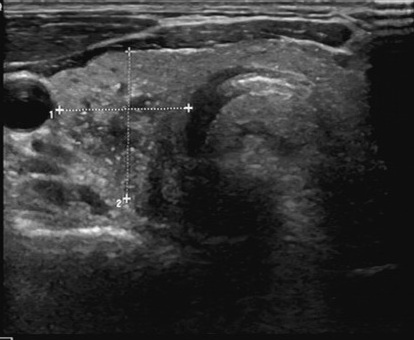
Grey-scale thyroid ultrasound image.
The image carries calipers.
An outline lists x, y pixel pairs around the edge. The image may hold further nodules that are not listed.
Finding: Thyroid nodule: [125, 75, 92, 83, 67, 110, 64, 132, 81, 156, 106, 178, 112, 189, 127, 195, 144, 186, 146, 174, 178, 107, 176, 96, 168, 89].
Biopsy outcome: malignant.